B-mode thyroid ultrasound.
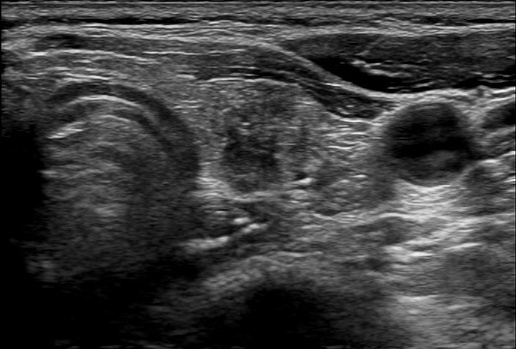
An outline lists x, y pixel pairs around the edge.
Findings: There is a thyroid nodule at [242, 91, 229, 102, 216, 123, 210, 156, 217, 178, 237, 191, 259, 195, 289, 191, 305, 183, 313, 171, 315, 124, 311, 110, 305, 102, 280, 92].
Cytology: malignant.